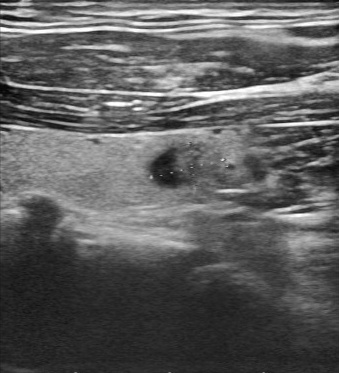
Still image from a thyroid ultrasound examination.
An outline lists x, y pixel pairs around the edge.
The nodule is at [146, 166, 147, 178, 153, 183, 170, 190, 193, 189, 221, 180, 229, 167, 229, 159, 227, 153, 217, 144, 196, 140, 169, 141, 155, 152].